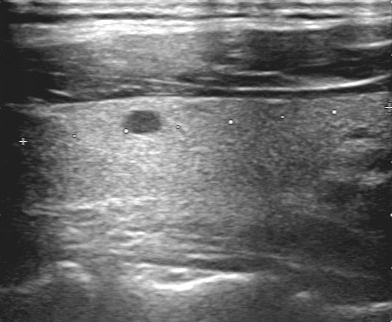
Grey-scale thyroid ultrasound image.
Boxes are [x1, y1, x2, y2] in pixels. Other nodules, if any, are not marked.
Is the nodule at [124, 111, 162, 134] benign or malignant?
Benign.